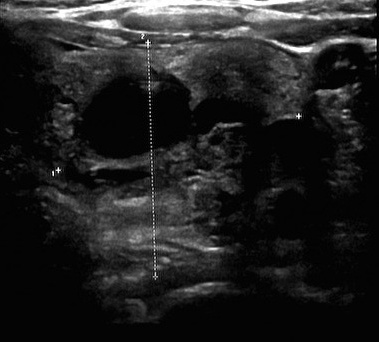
Grey-scale thyroid ultrasound image.
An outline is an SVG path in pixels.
Nodule: M56 108L47 126L53 172L88 212L122 230L180 242H245L299 223L311 206L314 165L301 118V74L280 54L220 44L147 48L91 76Z
Biopsy result: benign